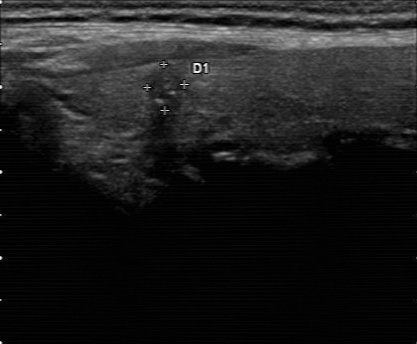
Neck ultrasound showing the thyroid, grey scale.
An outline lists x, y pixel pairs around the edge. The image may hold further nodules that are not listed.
The nodule is at [169, 62, 159, 66, 153, 71, 147, 86, 147, 96, 153, 108, 163, 112, 173, 110, 182, 101, 186, 95, 187, 81, 183, 72, 177, 66]. Its width is about a tenth of the image's. Needle biopsy: malignant.